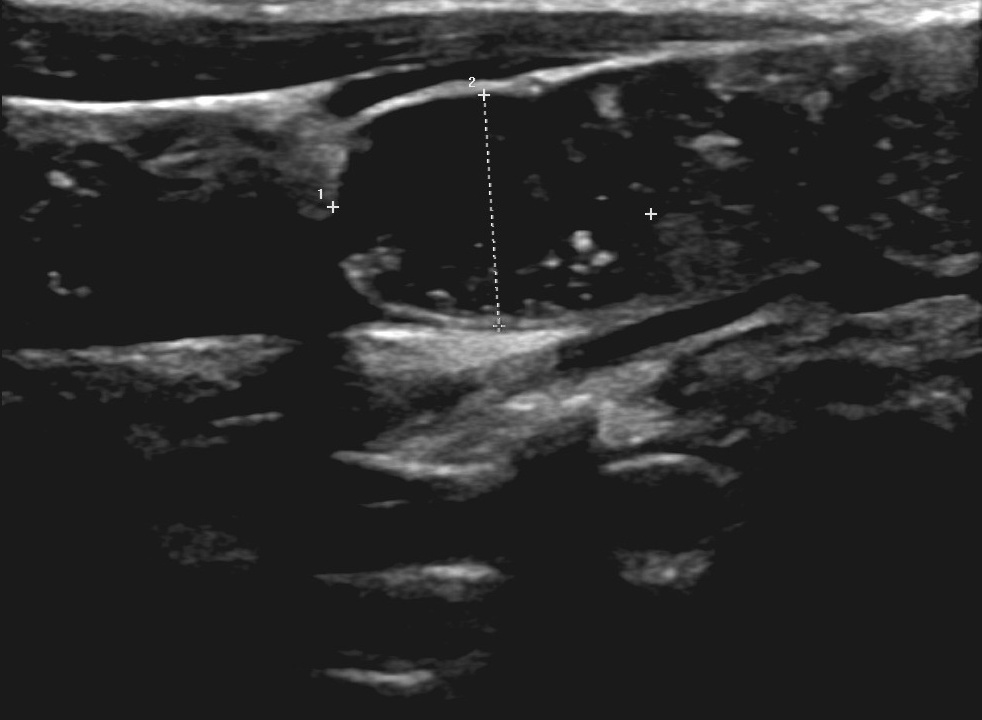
B-mode ultrasound of the thyroid.
Calipers are visible.
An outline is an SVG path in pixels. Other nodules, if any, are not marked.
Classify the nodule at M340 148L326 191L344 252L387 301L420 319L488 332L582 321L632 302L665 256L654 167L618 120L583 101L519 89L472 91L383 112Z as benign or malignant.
Malignant.